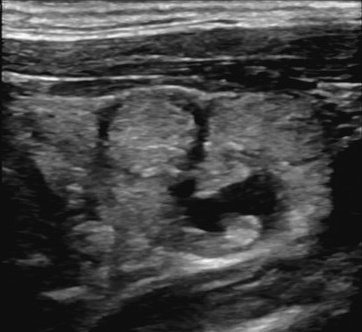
Grey-scale thyroid ultrasound image.
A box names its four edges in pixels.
Ultrasound: The nodule is at left=99, top=92, right=328, bottom=257.
Biopsy: benign.